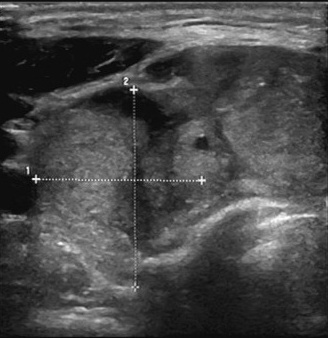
Thyroid sonogram, B-mode.
The image carries calipers.
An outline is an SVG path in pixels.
nodule: M205 88L172 84L144 90L111 83L69 93L39 110L24 147L32 224L60 245L76 247L102 277L128 289L140 284L160 253L182 247L238 194L240 156L221 124L216 98Z
biopsy: malignant